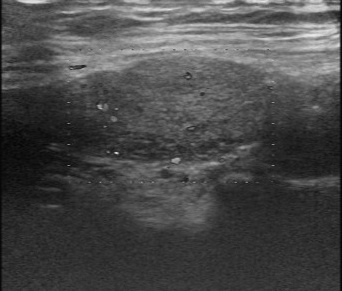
Thyroid ultrasound.
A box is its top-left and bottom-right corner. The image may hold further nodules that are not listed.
Biopsy-proven benign nodule at (50, 54), (282, 172). It spans about two thirds of the image width.